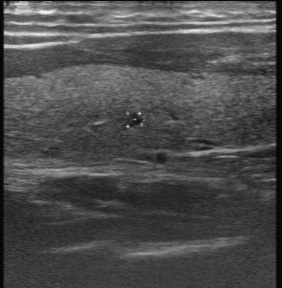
B-mode ultrasound of the thyroid.
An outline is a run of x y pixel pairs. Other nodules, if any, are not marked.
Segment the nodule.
144 113 138 109 127 111 124 117 127 126 138 127 145 124
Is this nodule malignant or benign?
It is recorded as benign.